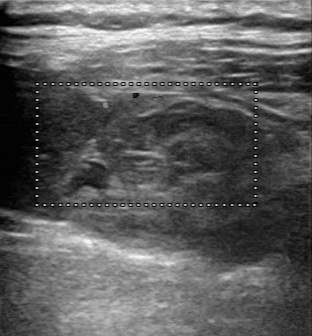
Ultrasound image of the thyroid gland.
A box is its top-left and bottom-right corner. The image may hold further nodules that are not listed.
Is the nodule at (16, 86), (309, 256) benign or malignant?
Benign.